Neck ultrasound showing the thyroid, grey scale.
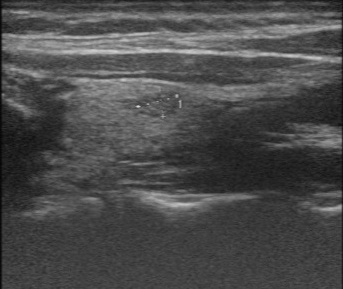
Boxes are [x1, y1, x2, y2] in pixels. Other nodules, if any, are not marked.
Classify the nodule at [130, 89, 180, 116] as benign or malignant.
Cytology from needle biopsy was benign.